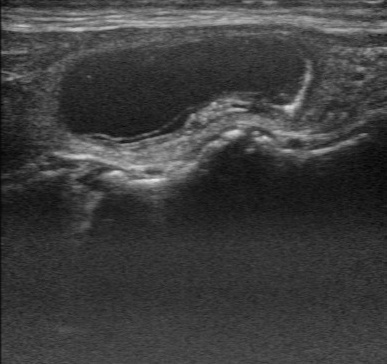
Still image from a thyroid ultrasound examination.
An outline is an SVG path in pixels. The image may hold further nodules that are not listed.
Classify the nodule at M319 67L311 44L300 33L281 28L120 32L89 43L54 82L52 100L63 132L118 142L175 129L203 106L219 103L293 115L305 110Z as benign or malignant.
Benign on needle biopsy.